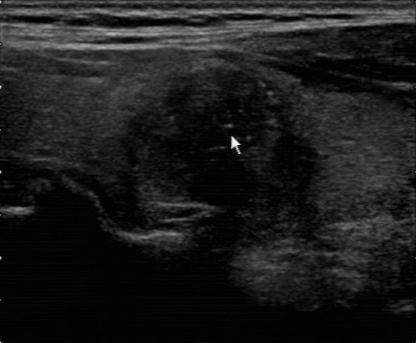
Neck ultrasound showing the thyroid, grey scale.
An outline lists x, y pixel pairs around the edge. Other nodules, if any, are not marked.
{"nodules": [{"outline": [128, 129, 128, 155, 137, 170, 148, 180, 192, 194, 228, 199, 278, 195, 305, 187, 321, 170, 321, 158, 295, 127, 281, 90, 266, 78, 235, 67, 206, 68, 174, 77, 167, 86, 165, 104, 146, 111]}], "biopsy": "malignant"}